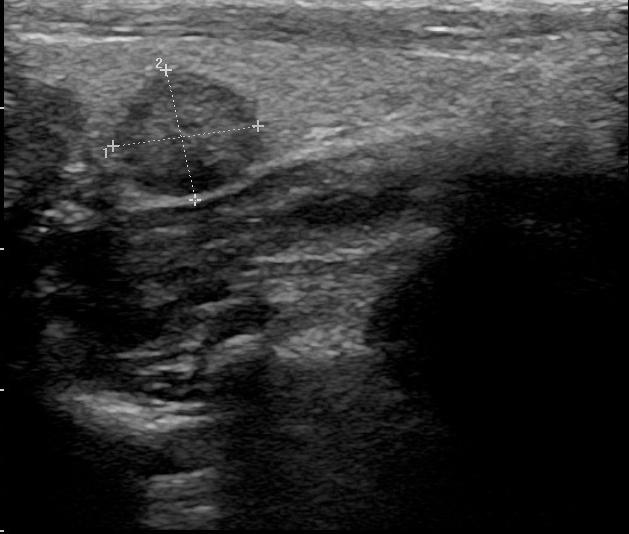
Thyroid sonogram, B-mode.
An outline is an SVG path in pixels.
Ultrasound: A nodule is marked at M166 68L147 75L123 99L109 129V149L119 168L137 188L161 198L192 201L250 174L266 149V128L252 102L237 88L193 69Z. It spans about a quarter of the image width.
Biopsy: malignant.